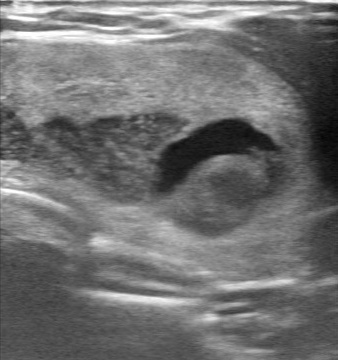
Grey-scale thyroid ultrasound image.
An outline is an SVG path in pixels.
A thyroid nodule, benign on biopsy, at M0 104V165L211 238L242 231L258 204L279 193L293 171L286 141L243 113L169 108L107 115Z.